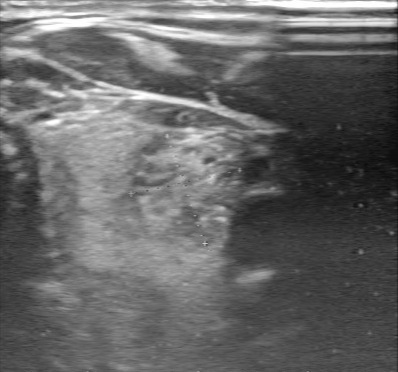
Still image from a thyroid ultrasound examination.
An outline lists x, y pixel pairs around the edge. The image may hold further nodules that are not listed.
Finding: The nodule is at [247, 128, 160, 130, 148, 135, 134, 149, 122, 177, 138, 232, 151, 242, 185, 254, 200, 256, 212, 251, 234, 218, 246, 171].
Biopsy outcome: malignant.